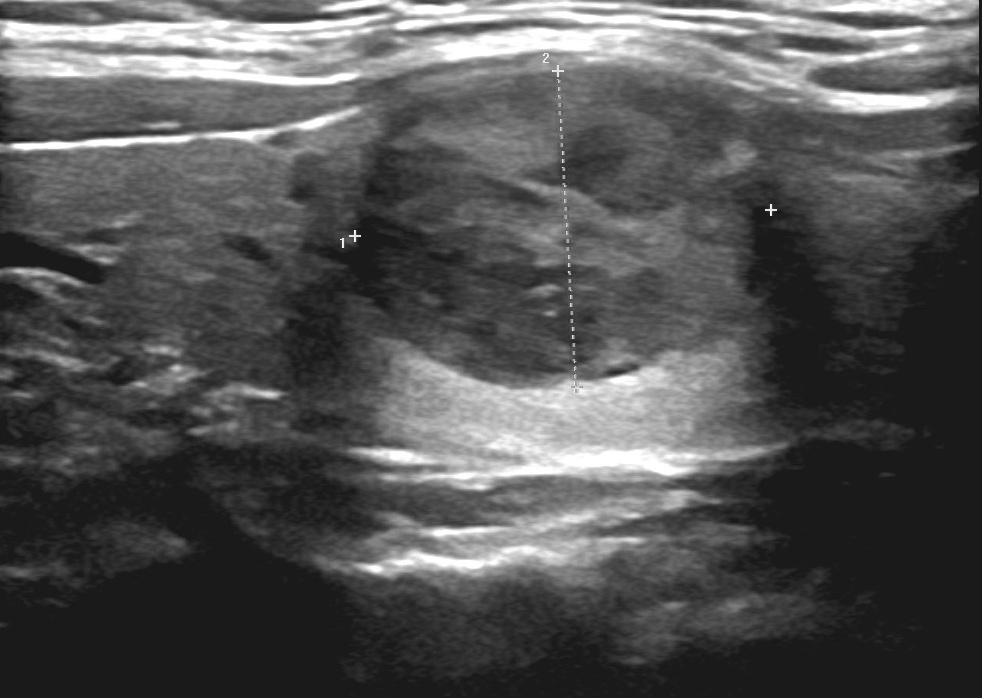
Thyroid sonogram, B-mode.
Calipers have been placed.
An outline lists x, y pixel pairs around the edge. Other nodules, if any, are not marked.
A focal thyroid nodule is seen at [400, 110, 365, 148, 336, 214, 339, 272, 394, 336, 467, 376, 552, 393, 609, 389, 710, 344, 767, 280, 777, 221, 769, 155, 737, 118, 673, 85, 545, 65]. Needle biopsy: malignant.